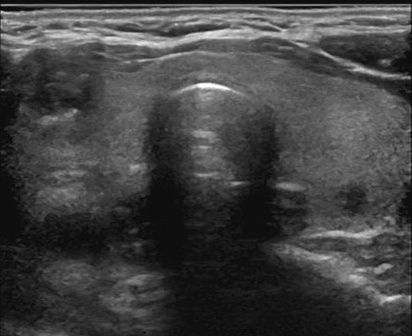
Grey-scale thyroid ultrasound image.
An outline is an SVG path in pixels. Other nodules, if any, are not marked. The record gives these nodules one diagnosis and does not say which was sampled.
Location 1: M106 74L77 61L69 60L48 68L33 84L27 98V106L37 117L45 120H59L86 112L97 106L108 96L110 82Z
Location 2: M369 191L361 186L341 190L334 196L336 206L341 212L348 215L360 214L366 211L370 204Z
Diagnosis: benign (for the image as a whole)